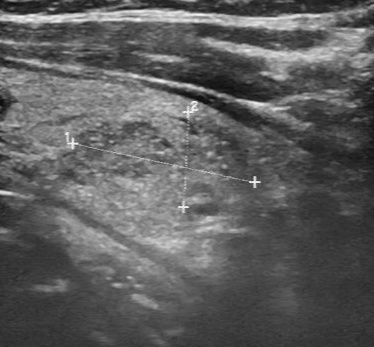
Grey-scale thyroid ultrasound image.
The image carries calipers.
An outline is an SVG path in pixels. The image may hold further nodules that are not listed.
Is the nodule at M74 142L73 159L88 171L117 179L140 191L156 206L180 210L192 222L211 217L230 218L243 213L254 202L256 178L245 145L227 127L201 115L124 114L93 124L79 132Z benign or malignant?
Benign.